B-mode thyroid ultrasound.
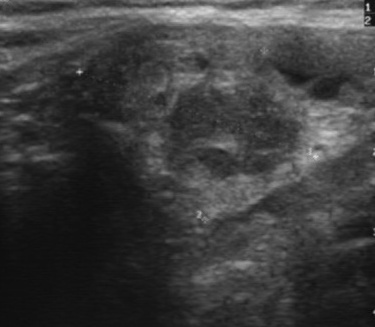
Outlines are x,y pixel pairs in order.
A nodule is marked at [77,65,81,97,124,142,147,191,161,206,195,221,234,221,305,176,317,158,310,116,297,89,270,57,237,40,149,33,120,41]. Benign on needle biopsy.